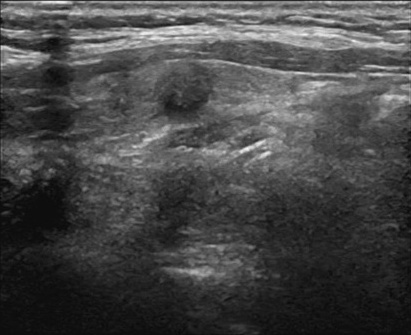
B-mode thyroid ultrasound.
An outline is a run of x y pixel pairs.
Nodule: 222 77 204 64 182 57 162 66 153 84 141 95 140 101 149 105 153 112 146 116 143 121 147 123 163 116 165 121 170 124 203 121 208 105 218 97
Biopsy result: malignant